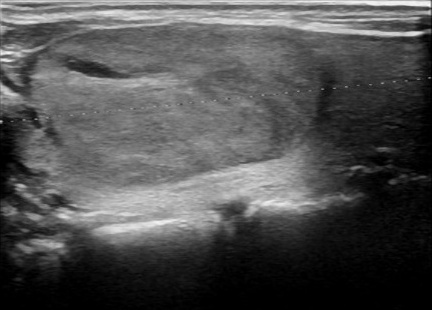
Neck ultrasound showing the thyroid, grey scale.
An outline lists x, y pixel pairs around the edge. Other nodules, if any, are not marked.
{"nodules": [{"outline": [27, 95, 44, 134, 71, 164, 110, 187, 177, 186, 274, 161, 308, 143, 327, 98, 323, 68, 296, 39, 231, 27, 126, 26, 57, 37, 35, 55]}], "biopsy": "benign"}